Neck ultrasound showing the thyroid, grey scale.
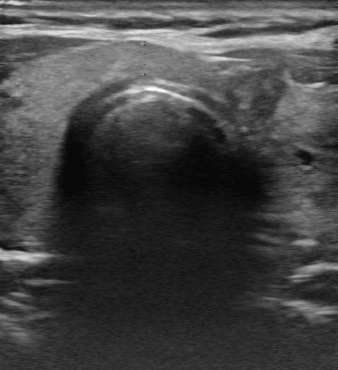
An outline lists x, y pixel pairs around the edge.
Findings: Thyroid nodule: [232, 72, 224, 79, 222, 84, 221, 100, 244, 124, 256, 125, 270, 121, 275, 111, 287, 96, 288, 88, 285, 79, 278, 73, 263, 69].
Cytology: malignant.